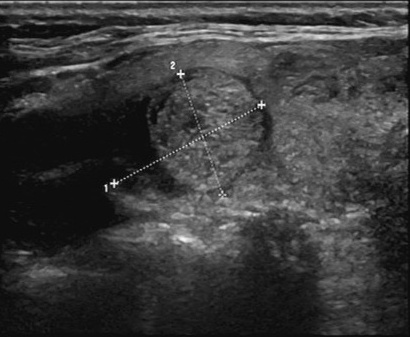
B-mode ultrasound of the thyroid.
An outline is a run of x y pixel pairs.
A thyroid nodule, benign on biopsy, at 171 67 159 74 149 91 148 141 153 162 164 179 185 192 216 192 228 188 258 161 264 147 266 117 251 86 235 73 213 65.